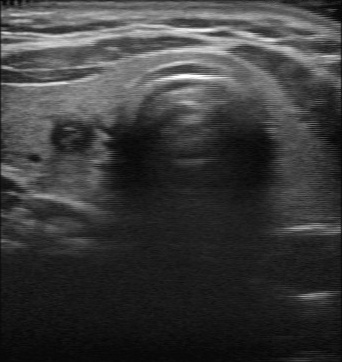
Thyroid sonogram, B-mode.
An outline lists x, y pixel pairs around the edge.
Biopsy-proven benign nodule at [53, 119, 48, 128, 46, 142, 52, 151, 64, 156, 81, 157, 87, 153, 95, 143, 96, 129, 81, 115, 71, 112]. It spans about a sixth of the image width.